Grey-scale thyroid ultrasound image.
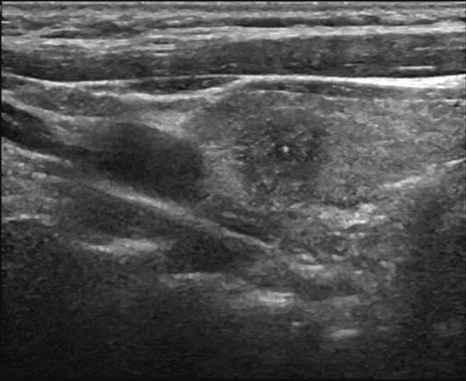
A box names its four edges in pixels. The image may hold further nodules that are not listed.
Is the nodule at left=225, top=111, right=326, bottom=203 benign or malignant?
It was benign on biopsy.